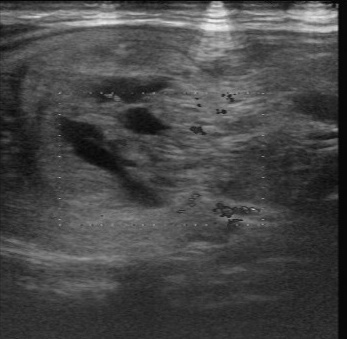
Still image from a thyroid ultrasound examination.
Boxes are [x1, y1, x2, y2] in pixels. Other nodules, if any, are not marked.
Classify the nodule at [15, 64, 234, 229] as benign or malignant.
Needle biopsy: benign.